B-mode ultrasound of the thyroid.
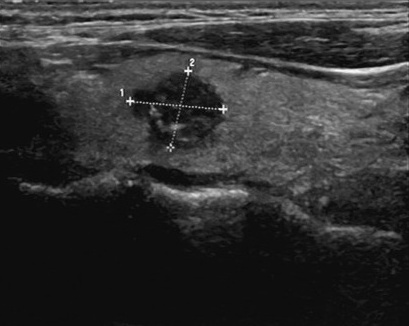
The image carries calipers.
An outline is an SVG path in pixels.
Ultrasound: A focal thyroid nodule is seen at M159 67L151 71L139 87L132 90L128 98L129 110L137 120L145 124L143 141L150 157L189 167L214 152L236 115L211 76L190 73L183 67Z.
Biopsy: malignant.